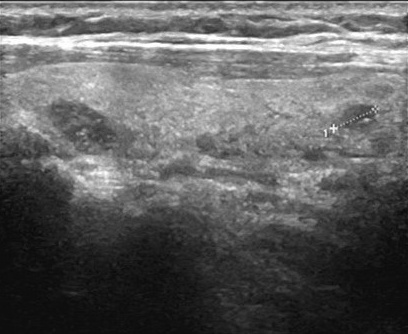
Still image from a thyroid ultrasound examination.
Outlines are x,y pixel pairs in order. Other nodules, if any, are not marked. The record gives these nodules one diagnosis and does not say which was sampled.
Findings: Two nodules are marked, from left to right: [44,108,55,132,79,154,100,157,116,155,132,147,140,137,131,127,77,99,56,97,50,100]; [337,121,337,128,350,133,363,133,373,131,379,109,378,106,371,104,350,104,346,106].
Recorded diagnosis: benign, recorded for the image as a whole.